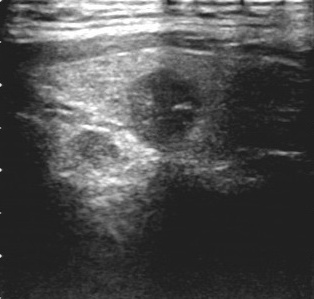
Thyroid sonogram, B-mode.
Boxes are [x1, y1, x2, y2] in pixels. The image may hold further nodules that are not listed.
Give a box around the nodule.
[126, 64, 207, 154]
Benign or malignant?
It was malignant on biopsy.